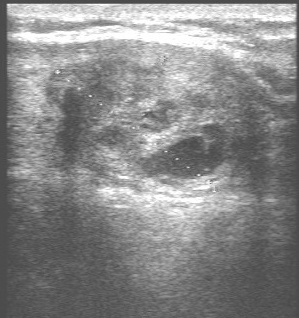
B-mode thyroid ultrasound.
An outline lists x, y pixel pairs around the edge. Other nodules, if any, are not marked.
{"nodules": [{"outline": [49, 67, 49, 109, 60, 146, 77, 164, 109, 180, 168, 192, 211, 188, 230, 179, 250, 160, 258, 129, 254, 85, 241, 62, 218, 47, 166, 39, 100, 40, 72, 49]}], "biopsy": "benign"}